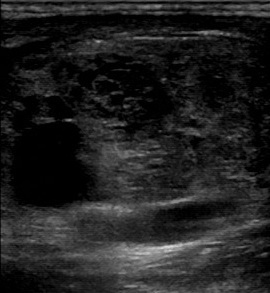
B-mode thyroid ultrasound.
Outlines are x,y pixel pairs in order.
A nodule is marked at [266,37,94,34,16,54,0,86,0,197,7,211,22,217,75,215,239,191,270,180]. Benign on needle biopsy.